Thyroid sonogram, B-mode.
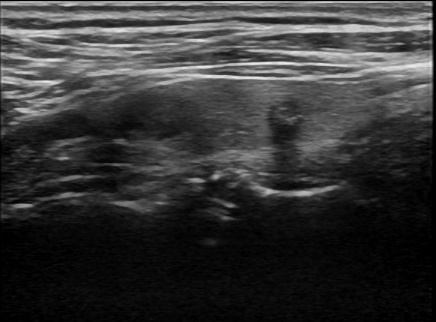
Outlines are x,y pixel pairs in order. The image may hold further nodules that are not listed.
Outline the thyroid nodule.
[294,95,277,98,269,102,266,112,267,123,270,135,276,146,288,146,296,144,301,113,299,101]
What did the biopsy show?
Cytology from needle biopsy was malignant.